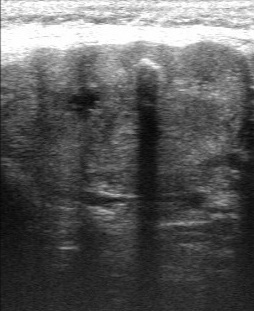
Neck ultrasound showing the thyroid, grey scale.
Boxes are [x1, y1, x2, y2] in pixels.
Benign nodule (needle biopsy): [127, 55, 170, 96]. Its width is about a sixth of the image's.